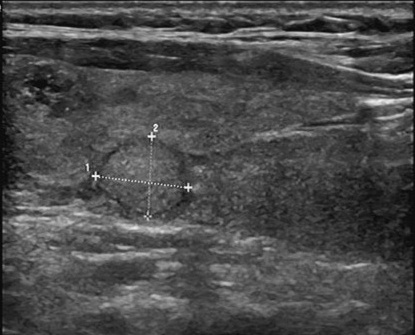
B-mode thyroid ultrasound.
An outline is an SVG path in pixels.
The nodule is at M128 140L111 150L92 170L90 185L97 195L138 219L155 218L182 204L185 189V166L179 155L146 139Z. It was benign on biopsy.